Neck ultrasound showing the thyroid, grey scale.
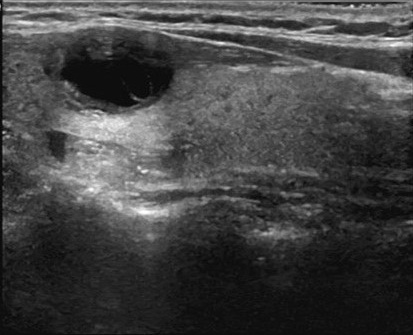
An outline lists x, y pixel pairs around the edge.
Thyroid nodule: [41, 52, 38, 61, 55, 102, 72, 114, 100, 122, 112, 117, 135, 117, 152, 106, 166, 90, 177, 69, 169, 50, 119, 31, 83, 33, 68, 41, 55, 42]. It spans about a third of the image width. Cytology from needle biopsy was benign.